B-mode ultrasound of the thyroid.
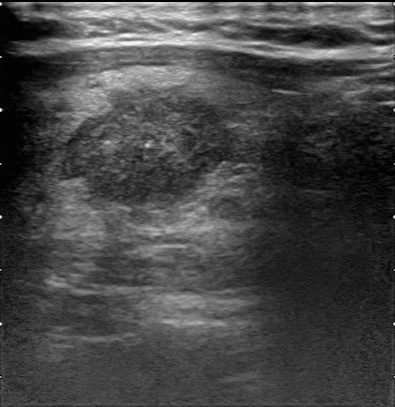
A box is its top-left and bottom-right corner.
Findings: A focal thyroid nodule is seen at (59, 84), (261, 207).
Cytology: malignant.